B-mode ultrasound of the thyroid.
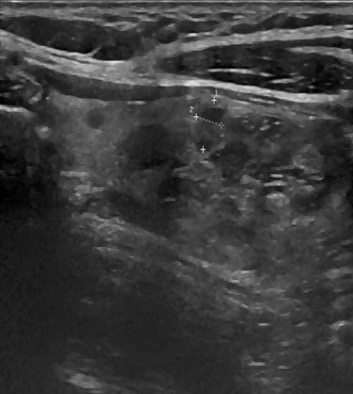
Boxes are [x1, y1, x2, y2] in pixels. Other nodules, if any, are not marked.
{"nodules": [{"box": [160, 96, 347, 247]}], "biopsy": "benign"}